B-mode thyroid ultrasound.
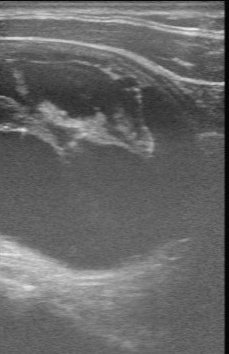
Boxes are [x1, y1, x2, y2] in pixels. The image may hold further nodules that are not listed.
{"nodules": [{"box": [3, 42, 205, 266]}], "biopsy": "benign"}